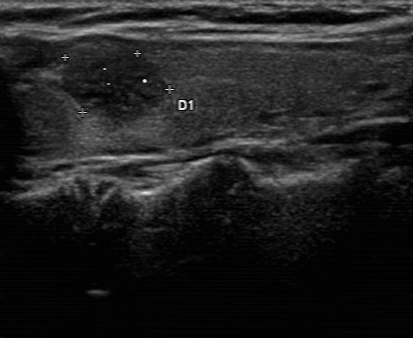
Thyroid sonogram, B-mode.
Calipers have been placed.
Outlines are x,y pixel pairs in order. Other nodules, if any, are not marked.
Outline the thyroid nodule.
[71,42,60,63,59,82,79,107,105,130,123,129,150,116,171,92,163,71,137,42,116,34,85,34]
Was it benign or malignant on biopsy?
Needle biopsy: malignant.